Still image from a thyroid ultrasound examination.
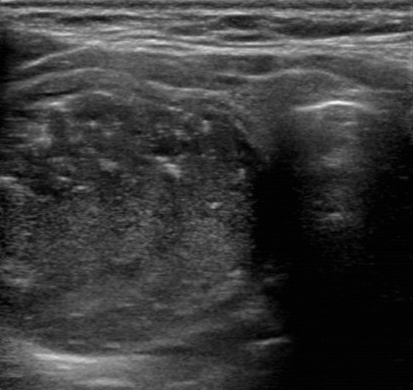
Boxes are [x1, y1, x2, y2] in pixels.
Ultrasound: Thyroid nodule: [0, 74, 260, 358].
Biopsy: malignant.